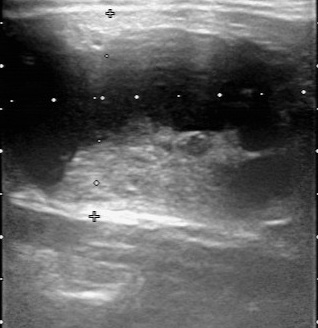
B-mode thyroid ultrasound.
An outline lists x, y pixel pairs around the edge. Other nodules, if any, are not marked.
A focal thyroid nodule is seen at [1, 27, 0, 165, 9, 192, 83, 215, 137, 213, 225, 228, 271, 228, 299, 212, 318, 168, 318, 77, 307, 46, 291, 35, 209, 15, 114, 7, 10, 19]. Needle biopsy: benign.